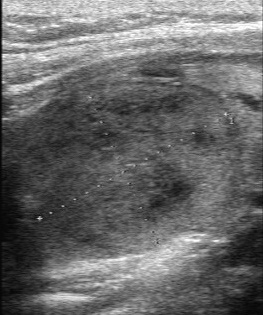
B-mode ultrasound of the thyroid.
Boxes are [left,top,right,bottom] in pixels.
Ultrasound: A focal thyroid nodule is seen at [2,59,252,264].
Biopsy: benign.